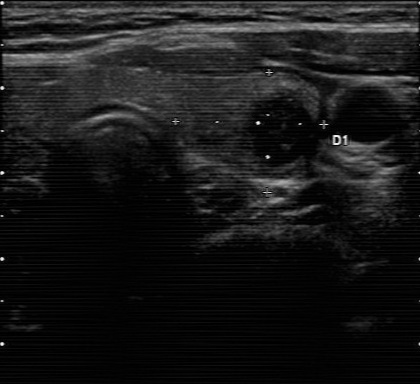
Neck ultrasound showing the thyroid, grey scale.
The image carries calipers.
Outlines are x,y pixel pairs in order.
Location: [285,91,267,95,250,109,245,123,244,138,252,155,260,164,274,168,288,167,303,158,311,146,317,128,315,113,311,107,299,96]
Cytology: benign